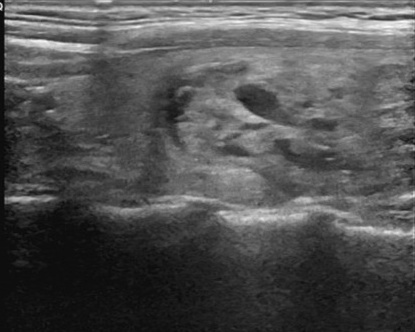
B-mode ultrasound of the thyroid.
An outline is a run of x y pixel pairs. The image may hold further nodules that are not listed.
A focal thyroid nodule is seen at 410 60 305 51 197 61 168 72 149 101 165 157 365 198 395 185 414 160. It spans about two thirds of the image width. Cytology from needle biopsy was benign.